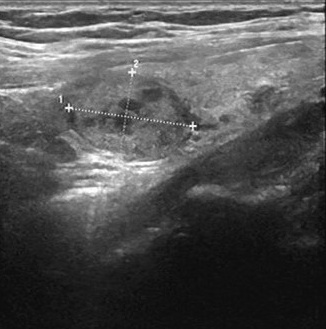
Thyroid sonogram, B-mode.
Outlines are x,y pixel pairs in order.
Malignant nodule (needle biopsy): [65,125,78,136,121,162,165,161,198,142,206,131,195,103,165,78,127,66,115,67,90,78,80,98,70,106]. It spans about two fifths of the image width.